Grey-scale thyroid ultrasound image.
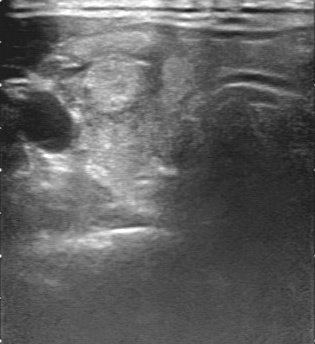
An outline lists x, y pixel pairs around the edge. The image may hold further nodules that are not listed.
A nodule is marked at [181, 28, 161, 21, 139, 21, 129, 26, 76, 31, 53, 42, 31, 66, 61, 109, 89, 133, 116, 129, 135, 138, 155, 139, 170, 122, 161, 102, 167, 59, 190, 56]. Cytology from needle biopsy was malignant.